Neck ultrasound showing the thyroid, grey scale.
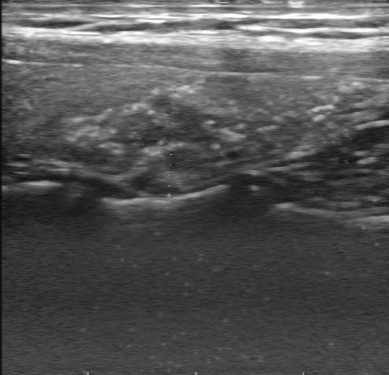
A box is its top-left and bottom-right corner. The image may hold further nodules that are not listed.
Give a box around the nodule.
(35, 72), (382, 202)
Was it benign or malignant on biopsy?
Malignant.